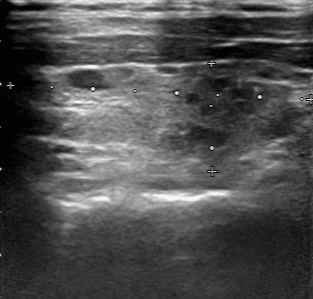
B-mode ultrasound of the thyroid.
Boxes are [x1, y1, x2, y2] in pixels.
Benign nodule (needle biopsy): [153, 60, 301, 171].